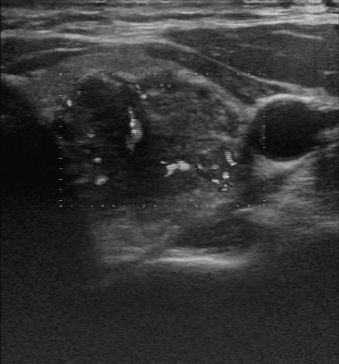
Still image from a thyroid ultrasound examination.
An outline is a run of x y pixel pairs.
There is a thyroid nodule at 54 92 47 123 64 157 71 190 90 221 131 228 219 205 235 187 247 149 246 109 206 75 182 65 120 59 83 70.